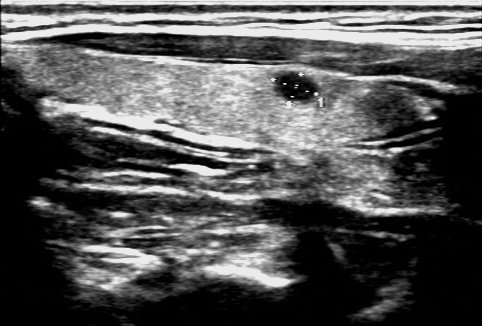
B-mode thyroid ultrasound.
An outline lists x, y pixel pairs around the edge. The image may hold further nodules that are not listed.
{"nodules": [{"outline": [270, 72, 270, 89, 273, 96, 278, 102, 287, 106, 302, 107, 310, 105, 320, 99, 325, 89, 314, 74, 307, 71, 288, 68, 277, 68]}], "biopsy": "malignant"}